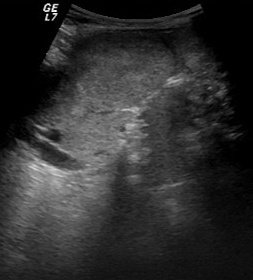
Grey-scale thyroid ultrasound image.
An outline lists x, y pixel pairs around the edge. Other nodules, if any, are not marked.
{"nodules": [{"outline": [175, 31, 105, 28, 77, 34, 20, 131, 19, 143, 36, 161, 74, 175, 90, 174, 113, 163, 120, 155, 120, 140, 136, 106, 186, 65, 185, 42]}], "biopsy": "benign"}